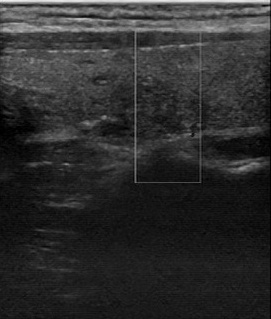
Thyroid ultrasound.
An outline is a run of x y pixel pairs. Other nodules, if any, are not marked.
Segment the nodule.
59 101 60 118 66 128 126 153 145 152 202 131 210 121 204 92 194 83 113 68 77 78
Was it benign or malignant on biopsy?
Cytology from needle biopsy was malignant.